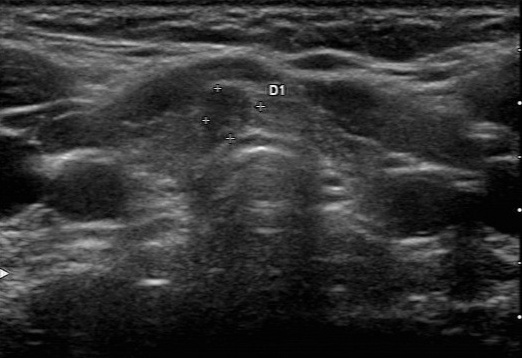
Grey-scale thyroid ultrasound image.
Calipers are visible.
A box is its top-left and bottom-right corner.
Finding: A nodule is marked at (194, 82), (253, 152).
Biopsy outcome: malignant.